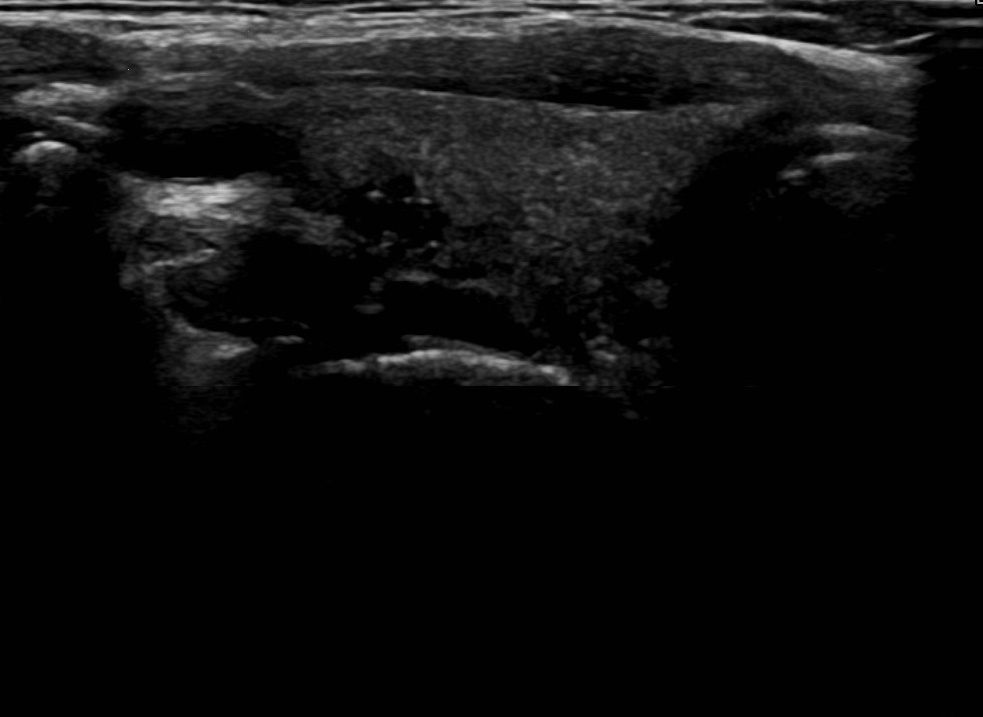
Still image from a thyroid ultrasound examination.
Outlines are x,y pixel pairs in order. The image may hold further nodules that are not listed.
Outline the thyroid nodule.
[94,133,126,200,122,257,167,321,262,364,504,356,579,378,616,371,634,339,631,315,587,261,487,209,362,108,290,89,120,79]
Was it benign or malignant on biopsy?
Malignant.